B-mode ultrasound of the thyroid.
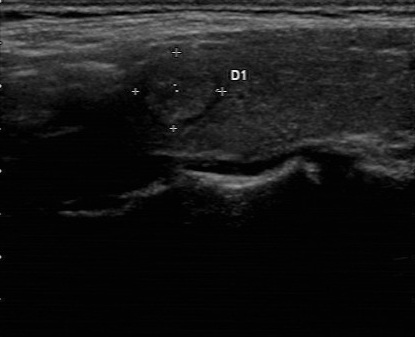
Calipers are visible.
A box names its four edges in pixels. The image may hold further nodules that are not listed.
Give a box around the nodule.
left=135, top=57, right=216, bottom=128
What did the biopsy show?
Benign on needle biopsy.